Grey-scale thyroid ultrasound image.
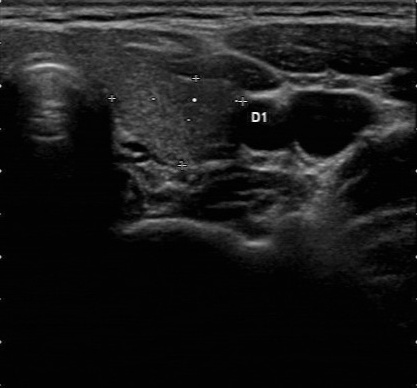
Calipers have been placed.
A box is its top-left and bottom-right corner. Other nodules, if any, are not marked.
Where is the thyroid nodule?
(164, 76), (195, 103)
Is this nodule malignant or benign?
Benign.